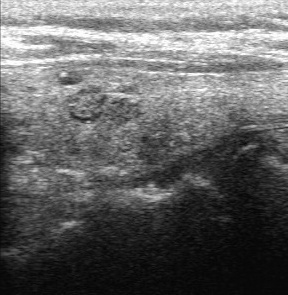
Thyroid sonogram, B-mode.
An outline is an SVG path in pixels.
Biopsy-proven benign nodule at M67 98V113L77 121L92 125L110 127L127 126L138 121L142 113V103L132 94L119 91L80 89Z.